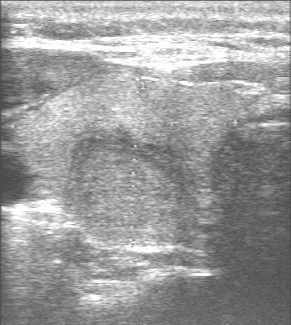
Thyroid sonogram, B-mode.
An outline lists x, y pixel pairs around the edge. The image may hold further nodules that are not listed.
{"nodules": [{"outline": [72, 132, 69, 152, 52, 195, 54, 207, 66, 221, 106, 248, 186, 247, 197, 243, 202, 230, 193, 161, 200, 151, 166, 142, 148, 129, 135, 133, 120, 121, 103, 128, 85, 124]}], "biopsy": "malignant"}